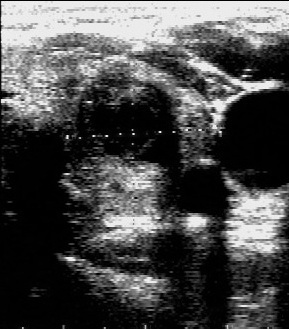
Grey-scale thyroid ultrasound image.
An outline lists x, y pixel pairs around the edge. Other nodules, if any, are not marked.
Biopsy-proven benign nodule at [102, 62, 84, 74, 72, 91, 64, 127, 69, 171, 89, 206, 102, 218, 121, 226, 149, 225, 162, 219, 175, 191, 183, 155, 177, 109, 162, 84, 145, 67, 126, 60]. Its width is about two fifths of the image's.